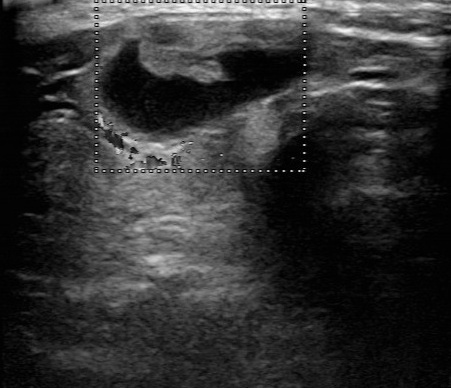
Ultrasound image of the thyroid gland.
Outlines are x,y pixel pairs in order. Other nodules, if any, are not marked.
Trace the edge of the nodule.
[318,38,298,27,277,36,200,39,175,48,129,38,104,66,101,93,122,126,158,142,170,141,231,110,287,91,314,72]
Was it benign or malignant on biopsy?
Needle biopsy: benign.